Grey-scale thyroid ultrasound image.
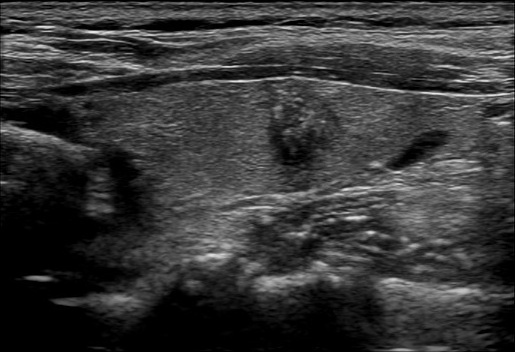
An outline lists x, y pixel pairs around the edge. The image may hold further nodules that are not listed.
{"nodules": [{"outline": [323, 91, 312, 89, 290, 90, 279, 97, 271, 107, 267, 120, 266, 140, 278, 164, 293, 168, 310, 166, 329, 158, 339, 150, 344, 136, 341, 112, 336, 102]}], "biopsy": "malignant"}